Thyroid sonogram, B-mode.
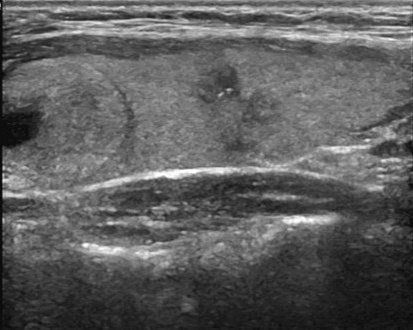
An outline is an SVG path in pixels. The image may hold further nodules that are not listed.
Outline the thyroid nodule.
M243 74L232 64L211 65L205 67L198 72L194 88L197 102L215 103L225 102L238 98L244 92Z
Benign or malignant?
Malignant.